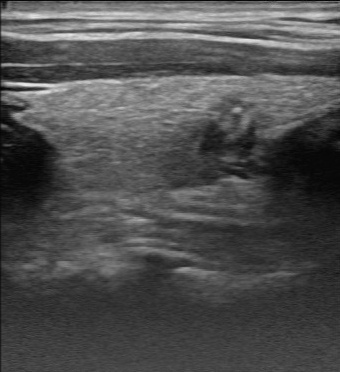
Thyroid sonogram, B-mode.
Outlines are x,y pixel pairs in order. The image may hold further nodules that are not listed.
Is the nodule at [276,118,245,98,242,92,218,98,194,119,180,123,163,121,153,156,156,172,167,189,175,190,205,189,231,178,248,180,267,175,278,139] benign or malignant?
Malignant.